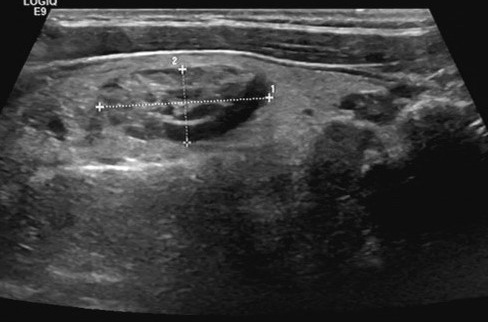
B-mode ultrasound of the thyroid.
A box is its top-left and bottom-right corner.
Location: (96, 62), (273, 144)
Cytology: benign